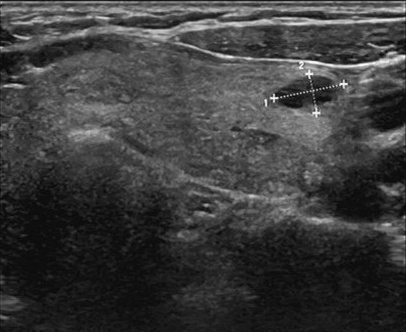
Grey-scale thyroid ultrasound image.
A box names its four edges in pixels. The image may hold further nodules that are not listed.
The nodule is at left=274, top=73, right=339, bottom=119. Its width is about a sixth of the image's. It was benign on biopsy.